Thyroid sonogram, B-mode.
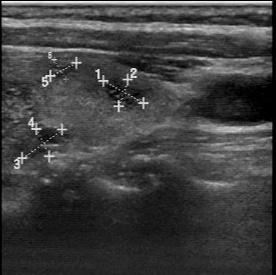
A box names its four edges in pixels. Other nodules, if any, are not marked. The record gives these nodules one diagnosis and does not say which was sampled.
Three nodules are marked, from left to right: left=12, top=125, right=61, bottom=172; left=38, top=53, right=79, bottom=83; left=101, top=75, right=150, bottom=108. The diagnosis recorded for this image is benign.